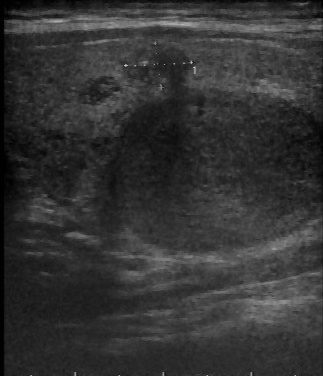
Neck ultrasound showing the thyroid, grey scale.
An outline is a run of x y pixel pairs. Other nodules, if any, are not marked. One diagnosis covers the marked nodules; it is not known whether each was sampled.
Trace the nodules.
There are two marked nodules (left to right): 117 113 100 173 108 225 136 247 171 259 205 257 293 233 322 217 321 139 304 113 258 89 201 86; 193 62 189 55 178 46 141 47 135 49 120 60 118 65 121 79 136 87 155 91 171 88 185 81 192 71.
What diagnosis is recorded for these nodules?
The diagnosis recorded for this image is malignant.